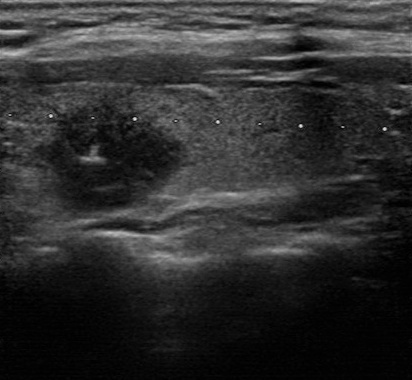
Still image from a thyroid ultrasound examination.
Calipers have been placed.
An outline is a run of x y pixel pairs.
Biopsy-proven malignant nodule at 188 141 156 113 136 87 119 87 90 101 50 106 46 129 36 145 33 168 57 195 62 209 85 215 125 211 144 202 188 164. Its width is about two fifths of the image's.